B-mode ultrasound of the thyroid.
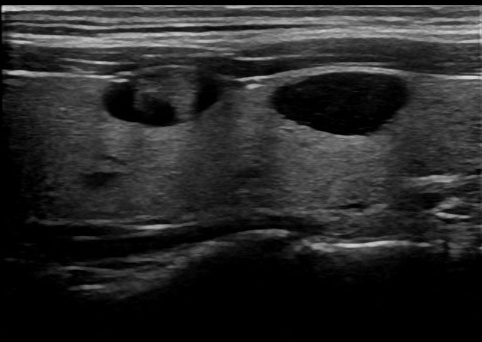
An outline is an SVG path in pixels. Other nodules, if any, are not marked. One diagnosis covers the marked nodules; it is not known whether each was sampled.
Two nodules are marked, from left to right: M246 84L205 66L157 64L136 70H117L105 86L100 101L106 115L129 125L183 127L222 105L230 89Z; M265 103L284 119L317 133L368 137L403 113L417 93L411 80L396 74L369 70H329L316 75L294 77L270 90Z. One diagnosis is recorded for this image: benign.